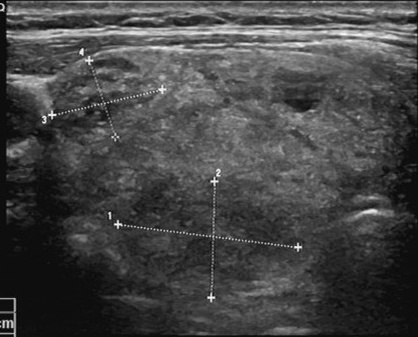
Neck ultrasound showing the thyroid, grey scale.
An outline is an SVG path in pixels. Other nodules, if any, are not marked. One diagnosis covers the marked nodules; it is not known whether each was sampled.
There are two marked nodules (left to right): M160 87L143 70L129 62L98 61L78 65L60 83L51 99L50 120L53 129L74 144L93 145L120 140L144 125L154 114L159 102Z; M116 224L114 239L134 276L168 293L205 298L265 283L286 274L302 252L294 222L276 198L221 180L170 185L136 203Z. One diagnosis is recorded for this image: benign.